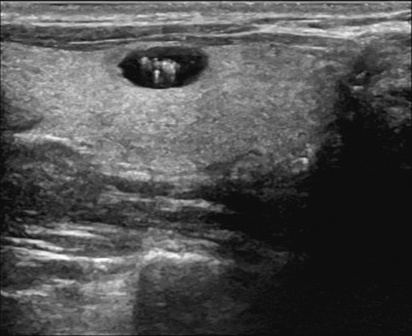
B-mode thyroid ultrasound.
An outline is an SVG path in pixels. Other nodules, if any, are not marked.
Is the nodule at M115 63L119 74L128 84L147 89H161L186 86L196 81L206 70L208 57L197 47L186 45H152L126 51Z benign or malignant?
Benign.